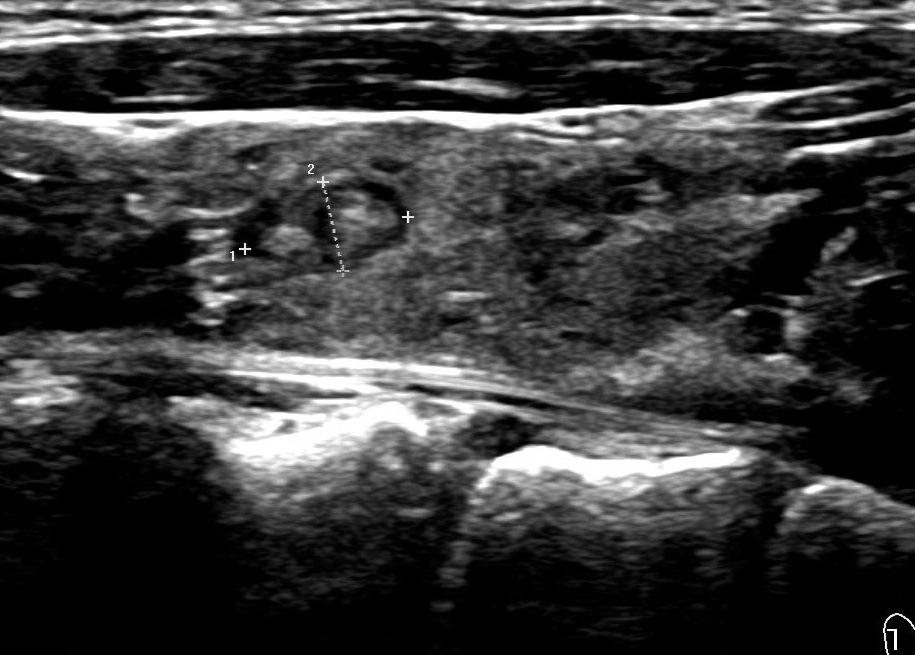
Thyroid sonogram, B-mode.
The image carries calipers.
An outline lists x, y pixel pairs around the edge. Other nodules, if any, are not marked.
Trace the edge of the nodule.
[406, 192, 381, 177, 337, 177, 323, 183, 289, 180, 250, 204, 228, 212, 227, 255, 307, 278, 366, 268, 410, 243, 412, 216]
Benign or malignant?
Biopsy result: benign.